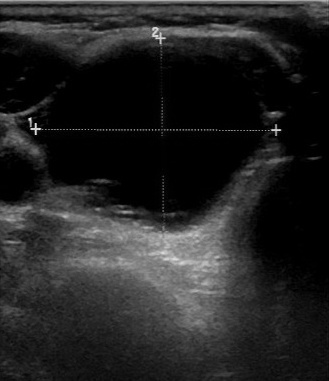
Thyroid sonogram, B-mode.
Calipers have been placed.
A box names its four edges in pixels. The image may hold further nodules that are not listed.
A focal thyroid nodule is seen at left=12, top=36, right=290, bottom=236. Benign on needle biopsy.